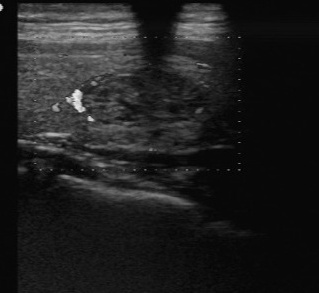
Ultrasound image of the thyroid gland.
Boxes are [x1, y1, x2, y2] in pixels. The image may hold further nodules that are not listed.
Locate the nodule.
[72, 72, 211, 122]
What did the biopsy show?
Benign.